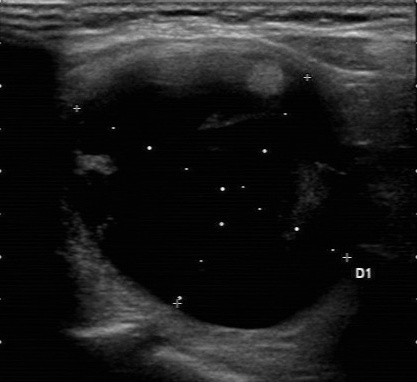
Grey-scale thyroid ultrasound image.
Calipers are visible.
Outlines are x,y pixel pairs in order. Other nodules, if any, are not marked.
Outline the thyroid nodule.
[91,81,71,125,77,214,91,247,128,285,194,323,242,331,299,320,340,294,353,254,355,203,345,112,326,79,264,52,202,51,135,59]
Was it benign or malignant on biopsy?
Benign.